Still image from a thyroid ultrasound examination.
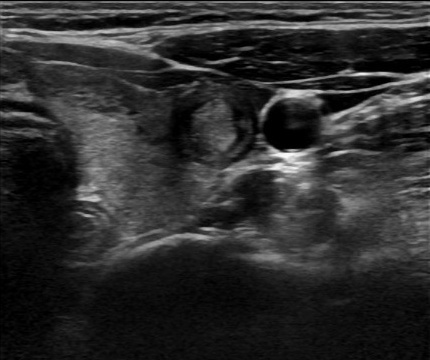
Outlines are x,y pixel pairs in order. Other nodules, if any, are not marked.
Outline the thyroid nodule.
[233,85,188,86,178,90,170,107,169,152,181,163,216,164,224,162,248,146,254,135,252,111]
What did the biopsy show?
Biopsy result: malignant.